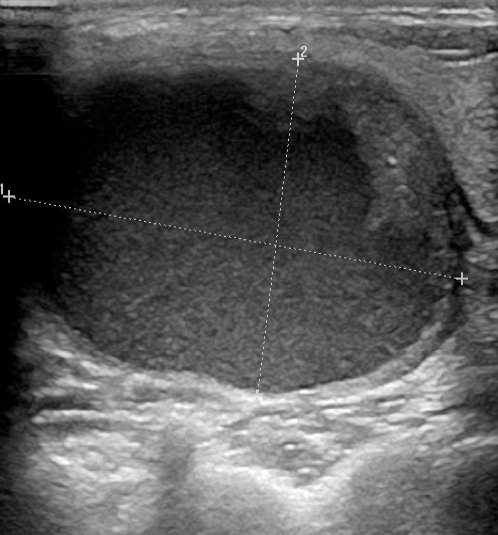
Neck ultrasound showing the thyroid, grey scale.
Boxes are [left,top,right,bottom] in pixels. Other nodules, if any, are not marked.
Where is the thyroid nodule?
[10,41,482,408]
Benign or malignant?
Benign.